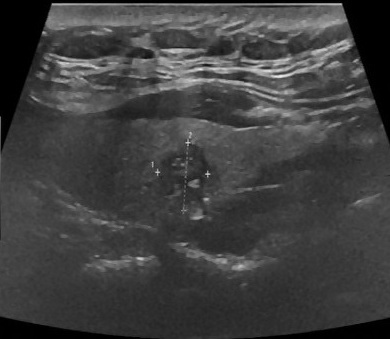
B-mode ultrasound of the thyroid.
The image carries calipers.
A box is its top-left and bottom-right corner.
Findings: The nodule is at (156, 140), (212, 212). Its width is about an eighth of the image's.
Cytology: malignant.